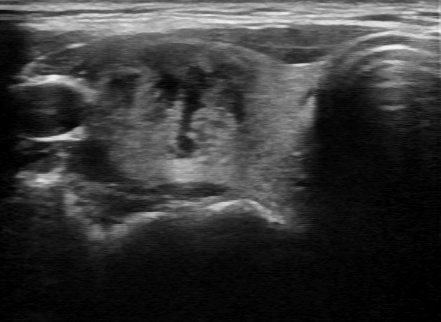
Thyroid sonogram, B-mode.
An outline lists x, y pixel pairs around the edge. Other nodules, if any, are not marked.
{"nodules": [{"outline": [109, 75, 107, 89, 113, 108, 128, 111, 127, 135, 140, 151, 168, 163, 250, 164, 267, 148, 273, 130, 271, 90, 264, 69, 247, 55, 182, 44, 144, 46, 130, 52]}], "biopsy": "benign"}